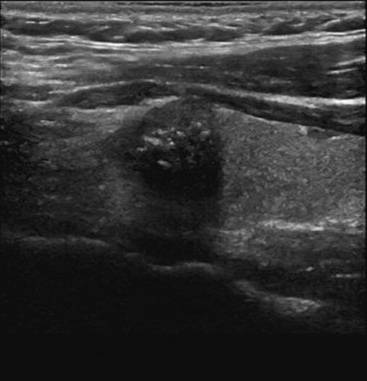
B-mode ultrasound of the thyroid.
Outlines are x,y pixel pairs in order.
There is a thyroid nodule at [224,186,223,131,211,103,188,94,145,110,126,113,90,146,113,173,148,189,164,201,200,201]. It was malignant on biopsy.